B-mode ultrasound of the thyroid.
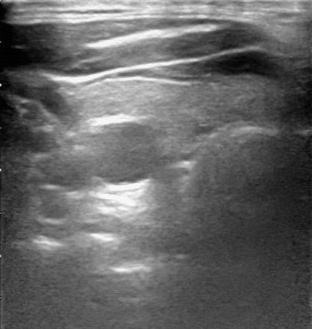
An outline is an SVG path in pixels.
A thyroid nodule, benign on biopsy, at M70 131L69 149L77 171L82 177L100 185L148 182L161 178L167 170L175 145L174 136L168 126L161 120L145 114H97L76 123Z.